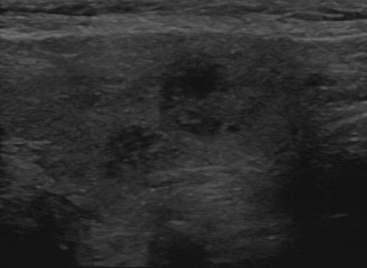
Grey-scale thyroid ultrasound image.
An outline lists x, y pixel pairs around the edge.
Biopsy-proven benign nodule at [165, 66, 157, 81, 156, 95, 158, 110, 166, 123, 210, 140, 227, 139, 238, 135, 245, 129, 250, 119, 250, 108, 242, 85, 230, 70, 192, 54, 176, 58].